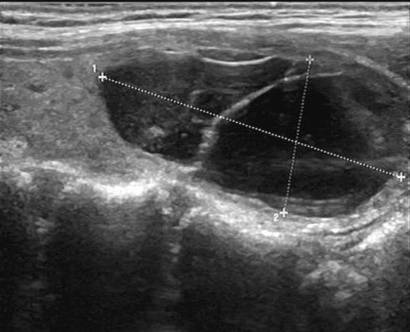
Neck ultrasound showing the thyroid, grey scale.
Calipers have been placed.
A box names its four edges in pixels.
A thyroid nodule, benign on biopsy, at left=98, top=40, right=406, bottom=215.